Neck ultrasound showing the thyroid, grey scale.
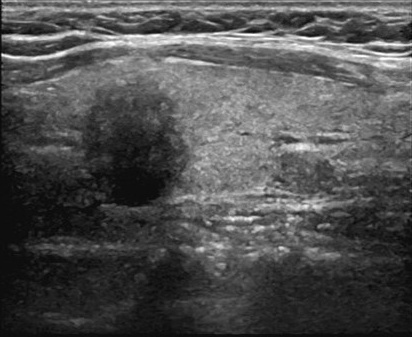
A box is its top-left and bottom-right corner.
Malignant nodule (needle biopsy): (81, 75), (188, 208). Its width is about a quarter of the image's.